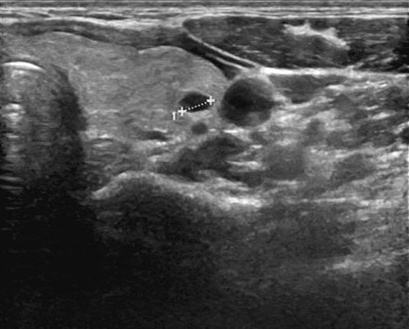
Grey-scale thyroid ultrasound image.
Calipers are visible.
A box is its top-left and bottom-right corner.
nodule: (177, 90), (213, 114)
diagnosis: benign